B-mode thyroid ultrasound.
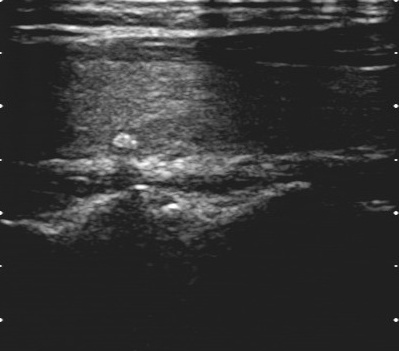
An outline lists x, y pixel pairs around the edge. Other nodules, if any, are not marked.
Ultrasound: A nodule is marked at [111, 139, 110, 145, 116, 153, 130, 155, 143, 150, 144, 137, 135, 131, 120, 131].
Diagnosis: benign.